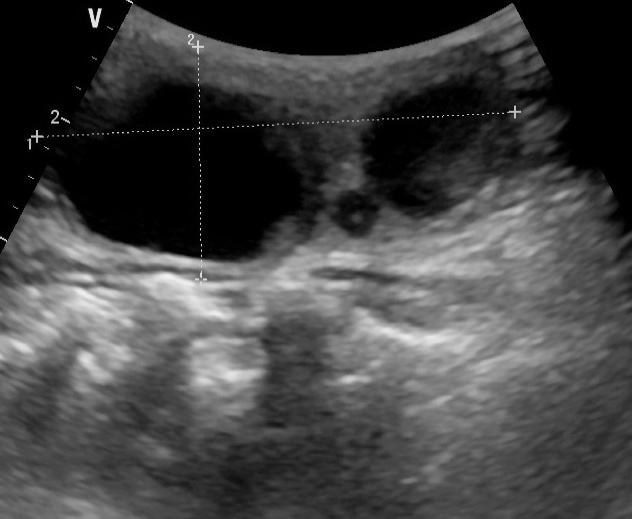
Still image from a thyroid ultrasound examination.
The image carries calipers.
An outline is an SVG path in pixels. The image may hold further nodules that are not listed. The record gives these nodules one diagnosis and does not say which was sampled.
Two areas are marked as nodules, from left to right: M38 173L40 184L81 229L107 244L233 267L289 259L314 237L323 215L325 152L308 113L278 95L207 81L189 67L102 84L81 95Z; M497 53L448 78L403 80L378 96L358 127L363 177L328 199V214L344 235L371 240L383 210L405 222L444 220L495 179L537 170L519 123L522 104Z (lobed; may hold touching nodules). One diagnosis is recorded for this image: malignant.